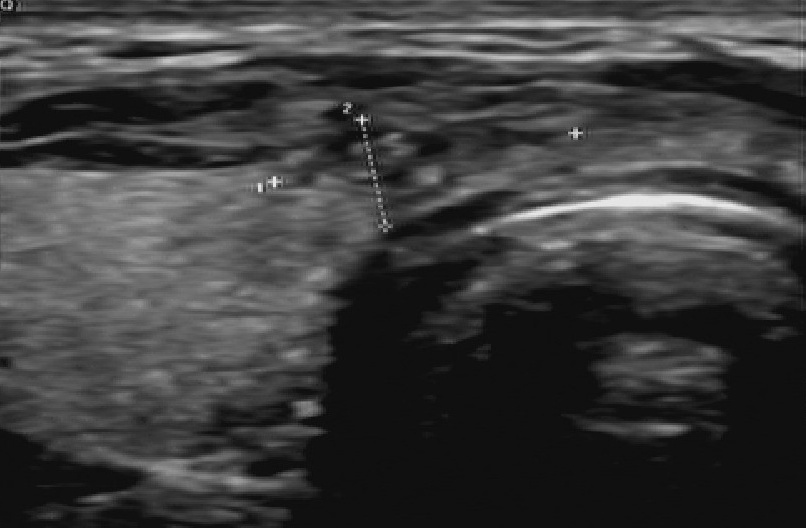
Still image from a thyroid ultrasound examination.
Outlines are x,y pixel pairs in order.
A thyroid nodule, malignant on biopsy, at [514,158,506,144,449,117,406,109,353,117,277,160,294,190,367,224,416,213,466,192]. Its width is about a quarter of the image's.